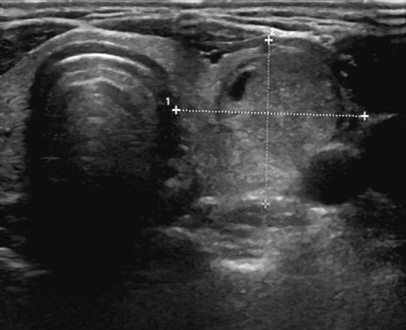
Thyroid sonogram, B-mode.
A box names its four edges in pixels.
Benign nodule (needle biopsy): left=218, top=48, right=344, bottom=150.